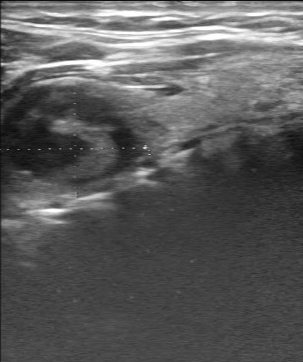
Thyroid sonogram, B-mode.
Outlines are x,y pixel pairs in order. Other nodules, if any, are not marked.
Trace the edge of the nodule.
[160,102,80,62,30,68,3,79,0,167,9,194,38,209,64,209,92,196,106,196,128,187,158,166,169,141,171,128]
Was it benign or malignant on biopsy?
Benign.